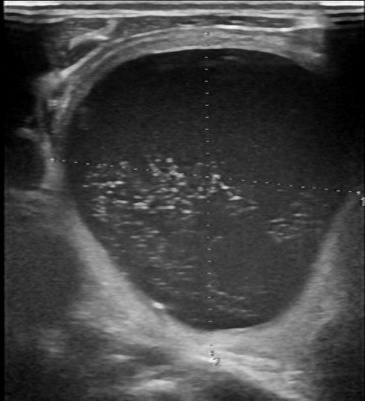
Thyroid sonogram, B-mode.
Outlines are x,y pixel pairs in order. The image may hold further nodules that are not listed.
A nodule is marked at [101,68,57,135,67,206,156,315,209,334,278,325,299,305,338,216,362,184,337,78,274,51,204,45,135,54]. Needle biopsy: benign.